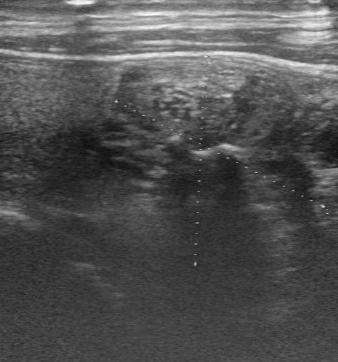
B-mode ultrasound of the thyroid.
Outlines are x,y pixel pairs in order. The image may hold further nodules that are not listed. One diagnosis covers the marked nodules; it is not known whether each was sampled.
There are two marked nodules (left to right): [110,91,113,112,194,150,239,139,258,142,273,131,300,132,306,109,303,98,286,83,254,70,216,63,163,62,122,67]; [308,113,299,138,302,154,313,165,326,171,338,171,338,111]. The diagnosis recorded for this image is benign.